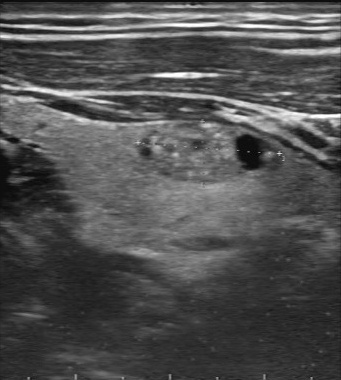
Still image from a thyroid ultrasound examination.
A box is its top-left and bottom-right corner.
nodule: (140, 117), (282, 187)
biopsy: benign